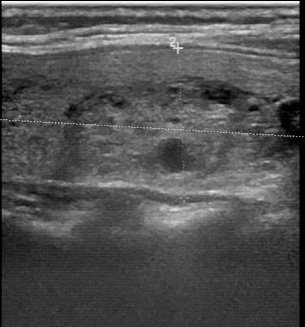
Grey-scale thyroid ultrasound image.
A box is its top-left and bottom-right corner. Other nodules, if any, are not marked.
A focal thyroid nodule is seen at (59, 78), (278, 178). Benign on needle biopsy.